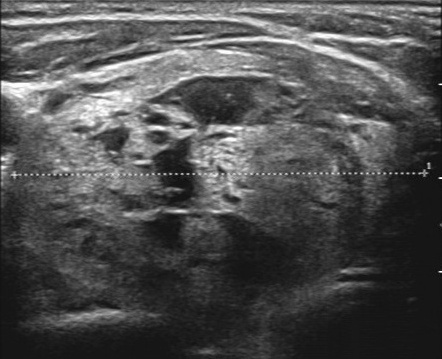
Grey-scale thyroid ultrasound image.
Calipers are visible.
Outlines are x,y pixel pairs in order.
Thyroid nodule: [352,134,287,85,244,75,190,78,90,133,61,159,49,188,52,257,80,294,121,309,164,313,220,307,355,254,364,230,366,168]. Biopsy result: benign.